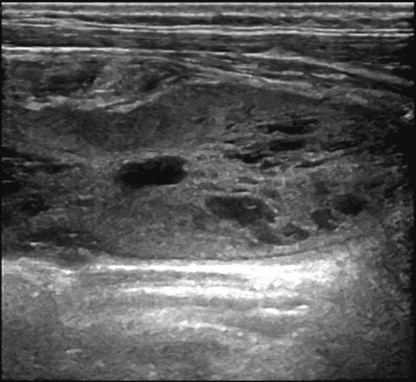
Grey-scale thyroid ultrasound image.
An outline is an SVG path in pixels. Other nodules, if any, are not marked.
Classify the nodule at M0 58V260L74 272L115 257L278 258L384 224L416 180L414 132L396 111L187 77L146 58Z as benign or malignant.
Benign.